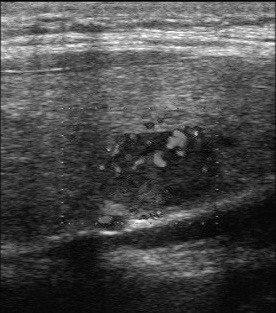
Ultrasound image of the thyroid gland.
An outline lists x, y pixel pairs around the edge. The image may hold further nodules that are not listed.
{"nodules": [{"outline": [231, 143, 218, 129, 200, 123, 163, 123, 132, 129, 92, 146, 84, 157, 85, 180, 108, 200, 129, 209, 202, 206, 216, 199, 225, 184]}], "biopsy": "benign"}